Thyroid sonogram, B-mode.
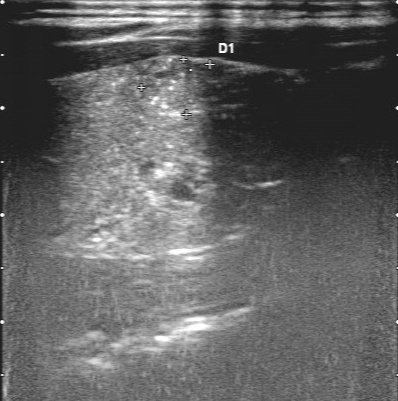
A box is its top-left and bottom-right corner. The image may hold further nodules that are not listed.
Biopsy-proven malignant nodule at (105, 55), (315, 219). It spans about half of the image width.